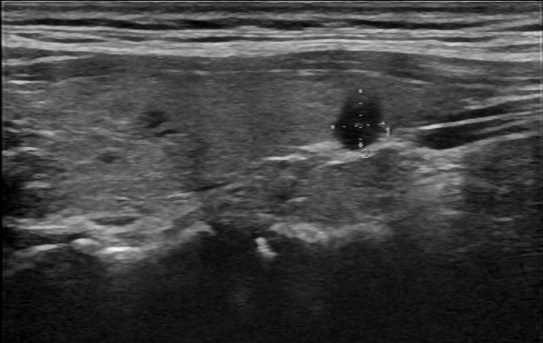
Neck ultrasound showing the thyroid, grey scale.
Calipers are visible.
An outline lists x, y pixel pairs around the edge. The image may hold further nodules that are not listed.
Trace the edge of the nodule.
[363, 88, 356, 89, 347, 94, 333, 117, 332, 130, 343, 147, 349, 150, 362, 150, 368, 148, 378, 140, 383, 133, 383, 105, 375, 92, 368, 91]
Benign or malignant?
Benign.